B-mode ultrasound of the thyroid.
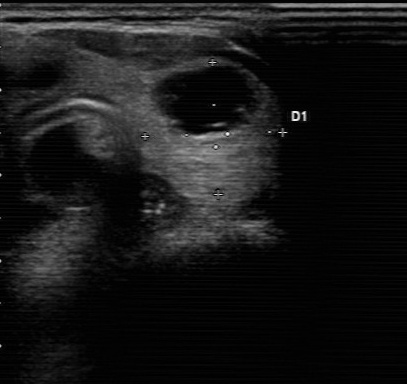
Calipers have been placed.
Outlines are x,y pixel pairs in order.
A focal thyroid nodule is seen at [267,100,263,84,255,73,239,65,201,66,174,72,153,86,148,94,148,108,158,122,183,141,199,148,218,148,240,139,262,114]. Biopsy result: benign.